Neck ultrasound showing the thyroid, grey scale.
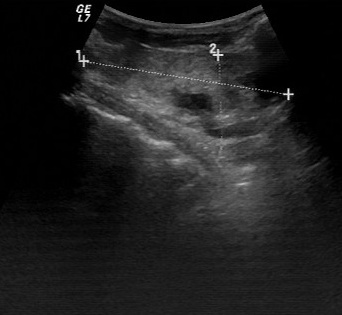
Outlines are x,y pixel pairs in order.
Benign nodule (needle biopsy): [82,58,82,69,93,87,218,143,257,128,294,98,282,76,246,56,119,45].